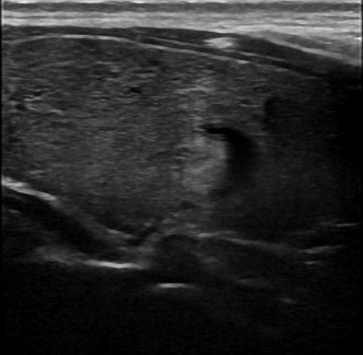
Still image from a thyroid ultrasound examination.
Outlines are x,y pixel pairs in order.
Finding: Thyroid nodule: [184,132,168,156,168,180,182,196,210,205,242,203,260,193,271,179,272,166,263,148,250,133,217,122]. It spans about a quarter of the image width.
Biopsy outcome: malignant.